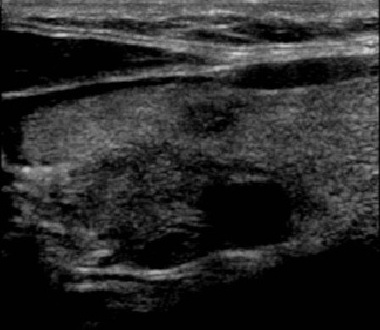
Thyroid sonogram, B-mode.
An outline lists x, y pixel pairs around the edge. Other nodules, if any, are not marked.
There is a thyroid nodule at [250, 98, 235, 93, 216, 96, 200, 94, 187, 95, 179, 102, 172, 113, 169, 139, 176, 142, 187, 141, 196, 144, 206, 140, 219, 144, 230, 141, 240, 129, 240, 118, 249, 108]. Its width is about a fifth of the image's. Cytology from needle biopsy was malignant.